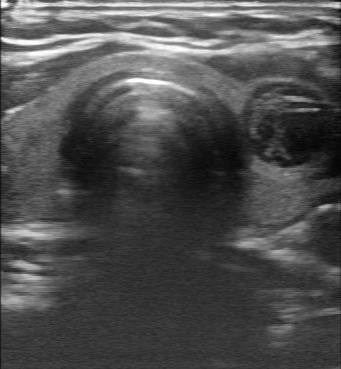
Still image from a thyroid ultrasound examination.
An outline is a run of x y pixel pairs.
A focal thyroid nodule is seen at 244 97 240 115 242 141 247 154 260 166 280 171 305 168 335 152 341 137 341 108 338 102 327 94 293 80 267 78 256 83. It spans about a third of the image width. Needle biopsy: benign.